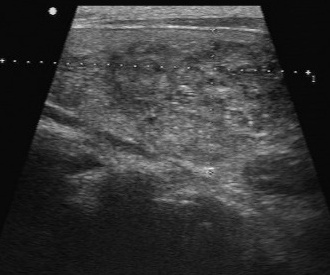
Still image from a thyroid ultrasound examination.
The image carries calipers.
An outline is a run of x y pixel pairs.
Location: 115 63 110 84 142 134 158 151 191 171 220 171 258 155 279 135 287 120 289 91 282 71 255 40 232 30 152 32 127 46
Cytology: benign